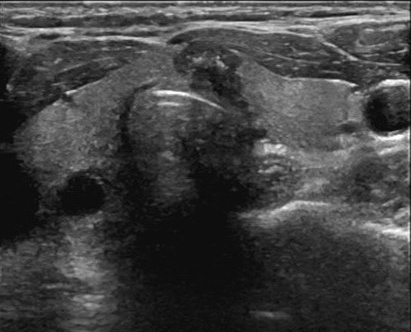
Grey-scale thyroid ultrasound image.
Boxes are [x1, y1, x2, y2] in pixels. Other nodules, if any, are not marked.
Ultrasound: Thyroid nodule: [172, 38, 245, 99].
Biopsy: malignant.